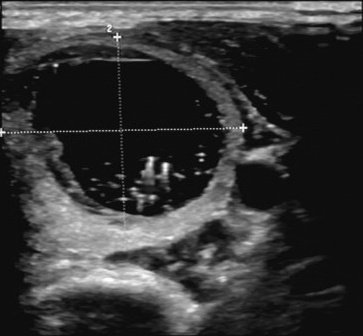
B-mode ultrasound of the thyroid.
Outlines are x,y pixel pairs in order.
Finding: Thyroid nodule: [6,59,4,152,49,236,68,257,98,264,166,251,202,237,226,219,246,135,231,91,206,64,170,45,95,31,30,41].
Biopsy outcome: benign.